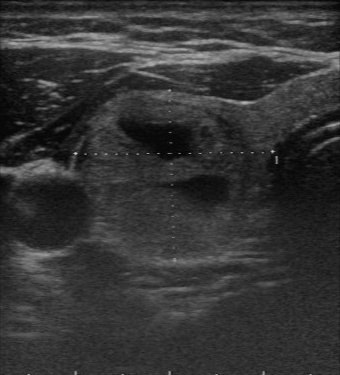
Thyroid sonogram, B-mode.
The image carries calipers.
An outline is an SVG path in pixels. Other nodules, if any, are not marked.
Ultrasound: A focal thyroid nodule is seen at M108 99L81 130L67 166L86 192V239L107 255L144 266L232 254L252 216L269 209L274 199L279 158L274 117L254 102L170 89H128Z.
Biopsy: malignant.